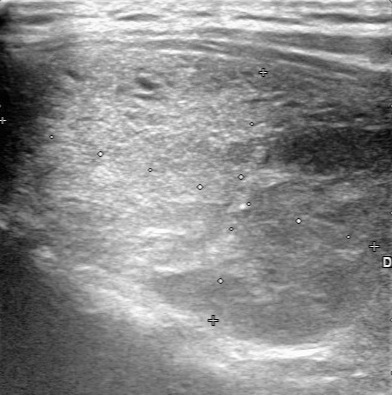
Still image from a thyroid ultrasound examination.
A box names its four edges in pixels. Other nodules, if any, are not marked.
The nodule is at left=8, top=42, right=392, bottom=349. Biopsy result: benign.